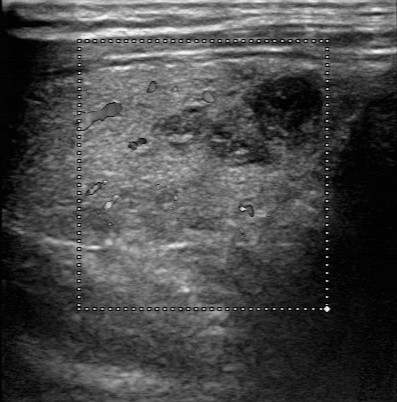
Thyroid ultrasound.
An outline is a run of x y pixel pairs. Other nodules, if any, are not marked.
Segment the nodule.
324 179 325 94 316 73 267 70 250 87 200 96 187 108 151 117 152 133 168 147 212 151 223 161 318 189
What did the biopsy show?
Benign.